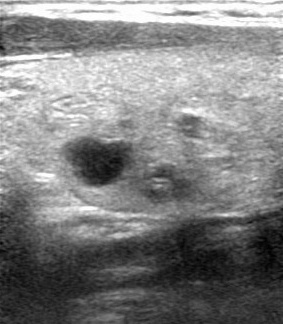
Still image from a thyroid ultrasound examination.
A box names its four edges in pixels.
Ultrasound: A focal thyroid nodule is seen at left=23, top=83, right=274, bottom=218.
Biopsy: benign.